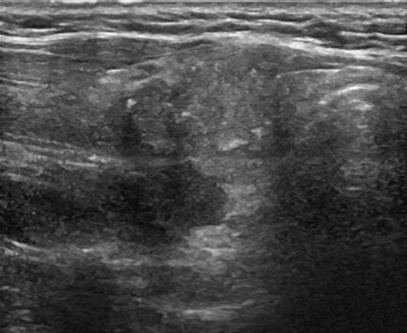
Still image from a thyroid ultrasound examination.
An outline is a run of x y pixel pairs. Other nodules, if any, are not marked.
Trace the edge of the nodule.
85 140 98 155 123 162 132 158 185 161 202 156 206 144 201 127 202 114 193 100 194 89 182 80 170 83 162 76 151 76 141 80 137 88 127 88 112 94 100 109 102 123 88 125
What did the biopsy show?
Malignant.